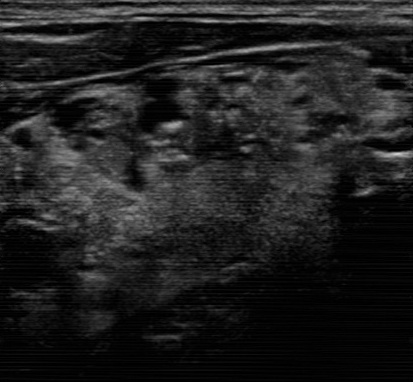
B-mode ultrasound of the thyroid.
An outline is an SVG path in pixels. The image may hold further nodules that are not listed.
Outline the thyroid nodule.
M392 109L368 61L341 43L281 45L74 79L45 89L44 127L83 169L139 198L199 173L221 210L254 228L323 155L363 138Z
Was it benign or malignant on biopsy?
Malignant.